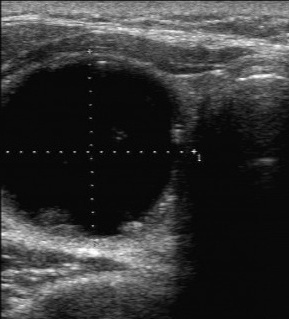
Grey-scale thyroid ultrasound image.
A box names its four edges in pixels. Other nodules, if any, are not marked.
Benign nodule (needle biopsy): left=0, top=55, right=190, bottom=245.